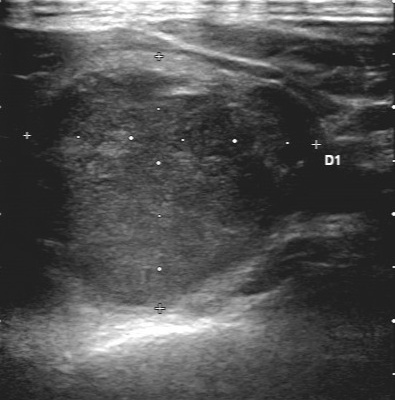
Thyroid sonogram, B-mode.
Calipers have been placed.
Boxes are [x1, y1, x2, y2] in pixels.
There is a thyroid nodule at [22, 62, 309, 306]. It spans about three quarters of the image width. It was benign on biopsy.